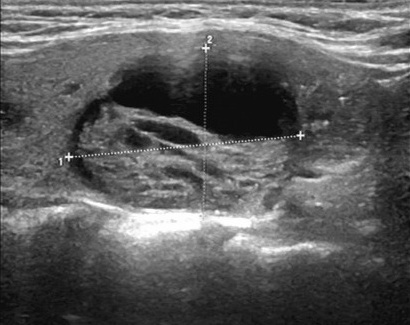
Thyroid sonogram, B-mode.
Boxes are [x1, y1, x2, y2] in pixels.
Findings: A nodule is marked at [68, 48, 304, 216].
Cytology: benign.